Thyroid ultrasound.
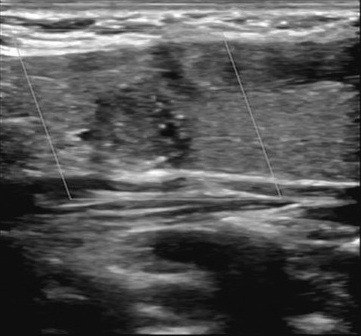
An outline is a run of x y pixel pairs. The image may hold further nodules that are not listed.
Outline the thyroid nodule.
185 48 160 39 148 46 139 71 95 87 93 107 75 132 83 161 121 174 203 172 198 121 189 115 186 102 205 105 208 91 190 77
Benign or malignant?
Biopsy result: malignant.